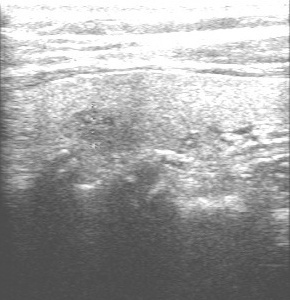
Thyroid sonogram, B-mode.
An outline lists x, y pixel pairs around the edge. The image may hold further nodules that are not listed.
There is a thyroid nodule at [63, 125, 71, 142, 77, 146, 89, 150, 114, 149, 121, 146, 126, 139, 126, 127, 124, 119, 121, 115, 112, 110, 95, 107, 86, 108, 67, 117]. It spans about a fifth of the image width. Biopsy result: benign.